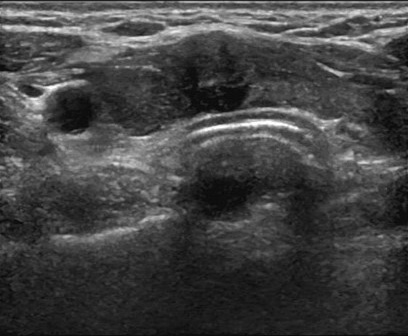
B-mode ultrasound of the thyroid.
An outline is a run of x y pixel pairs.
nodule: 225 39 217 46 204 48 189 55 178 72 178 91 190 104 208 115 236 112 247 102 252 89 252 79 243 55 234 51
biopsy: malignant